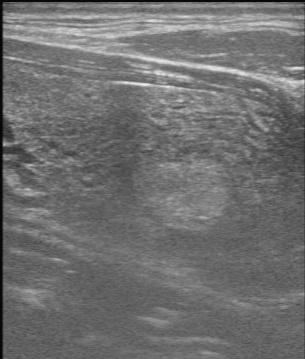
Neck ultrasound showing the thyroid, grey scale.
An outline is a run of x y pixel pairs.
A nodule is marked at 141 169 134 182 140 196 171 226 182 230 202 231 216 224 227 209 230 198 230 179 222 163 211 156 186 150. Cytology from needle biopsy was benign.